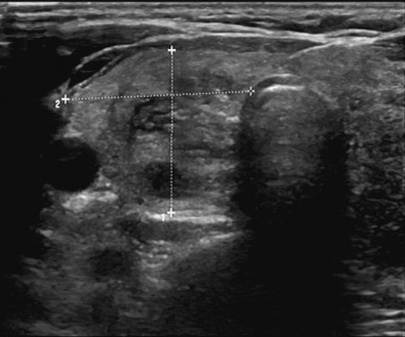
Thyroid sonogram, B-mode.
Calipers are visible.
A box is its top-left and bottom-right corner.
nodule: (121, 91), (234, 208)
biopsy: benign